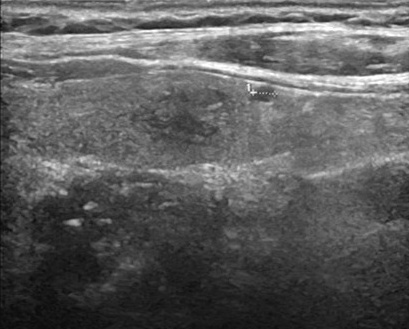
Still image from a thyroid ultrasound examination.
Calipers have been placed.
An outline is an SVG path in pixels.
A thyroid nodule, benign on biopsy, at M130 115L131 126L148 139L192 146L215 147L229 142L236 124L237 99L212 90L168 89L161 97L141 106Z.